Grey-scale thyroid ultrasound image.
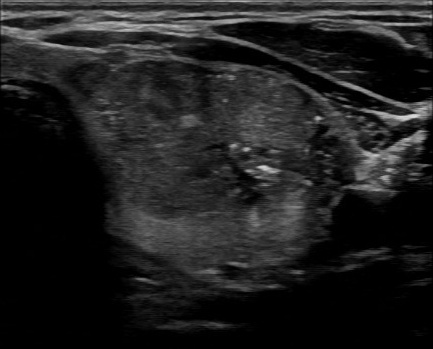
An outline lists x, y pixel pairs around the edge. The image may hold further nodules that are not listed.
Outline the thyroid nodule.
[57, 71, 84, 101, 124, 200, 149, 216, 210, 213, 268, 228, 337, 203, 360, 182, 360, 157, 333, 111, 276, 73, 197, 62, 112, 67, 87, 59]
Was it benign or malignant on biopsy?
Malignant on needle biopsy.